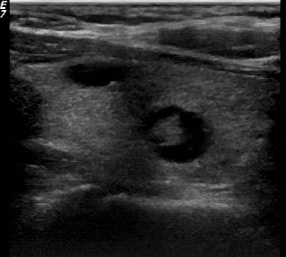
Thyroid sonogram, B-mode.
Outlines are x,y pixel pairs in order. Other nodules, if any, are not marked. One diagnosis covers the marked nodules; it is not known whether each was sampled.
There are two marked nodules (left to right): [60,68,74,84,85,87,119,88,128,86,136,78,141,67,137,62,128,59,100,57,71,60]; [138,119,133,136,151,153,168,162,183,164,210,152,214,144,213,128,209,116,187,106,155,109,151,113]. One diagnosis is recorded for this image: benign.